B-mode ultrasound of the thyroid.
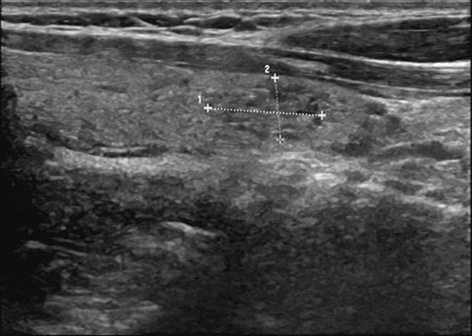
Calipers are visible.
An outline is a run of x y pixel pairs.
Biopsy-proven benign nodule at 209 104 208 114 217 128 232 134 262 140 289 140 302 137 315 129 321 121 322 107 313 92 287 77 276 75 247 77 217 93. Its width is about a quarter of the image's.